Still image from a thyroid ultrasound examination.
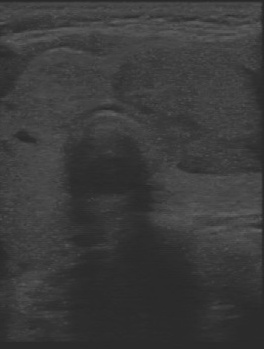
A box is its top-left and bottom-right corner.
A nodule is marked at (109, 45), (264, 176). It was benign on biopsy.